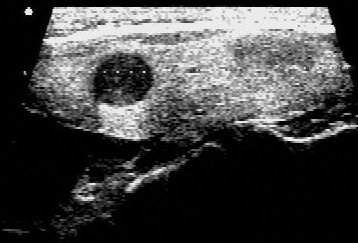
Grey-scale thyroid ultrasound image.
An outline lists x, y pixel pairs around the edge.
Ultrasound: A nodule is marked at [146, 56, 135, 52, 117, 52, 99, 56, 92, 61, 93, 69, 88, 77, 88, 89, 93, 103, 115, 108, 124, 108, 141, 103, 152, 91, 157, 77, 152, 64]. Its width is about a fifth of the image's.
Biopsy: benign.